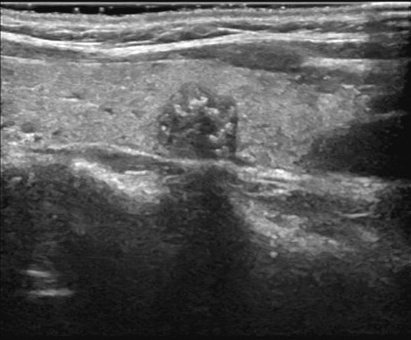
B-mode ultrasound of the thyroid.
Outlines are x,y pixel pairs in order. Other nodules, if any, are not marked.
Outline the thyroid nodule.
[162,94,154,124,154,141,161,152,172,159,206,163,233,156,238,149,239,128,234,106,230,101,203,85,192,83,175,86]
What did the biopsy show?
Needle biopsy: malignant.